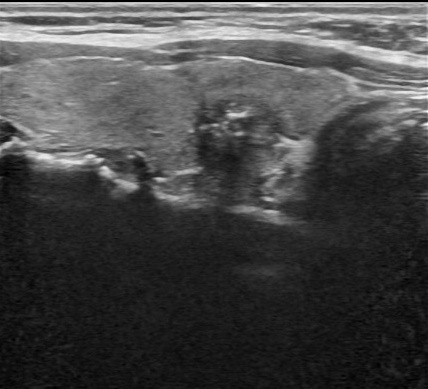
Grey-scale thyroid ultrasound image.
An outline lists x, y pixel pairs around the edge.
A focal thyroid nodule is seen at [192, 96, 196, 104, 183, 142, 190, 147, 193, 166, 202, 168, 191, 178, 192, 202, 205, 213, 244, 207, 277, 214, 287, 204, 306, 204, 321, 144, 306, 119, 256, 92, 239, 89, 219, 95, 202, 89]. Needle biopsy: malignant.